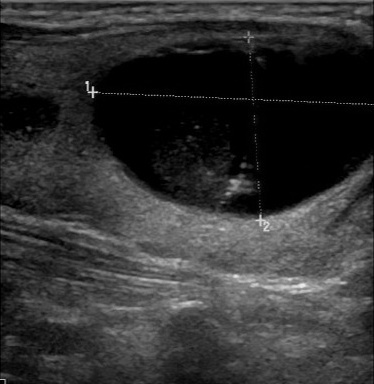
Neck ultrasound showing the thyroid, grey scale.
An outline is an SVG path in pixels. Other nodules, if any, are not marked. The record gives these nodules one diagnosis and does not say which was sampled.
Two nodules are marked, from left to right: M0 88V137L14 140H35L51 129L58 122L60 105L49 95L35 89Z; M374 46L352 31L309 19L220 26L95 74L86 113L106 157L144 195L196 215H268L339 185L374 157Z. One diagnosis is recorded for this image: benign.